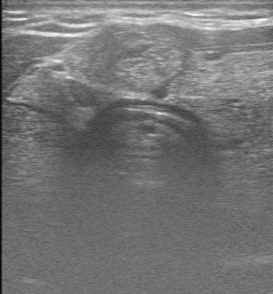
Still image from a thyroid ultrasound examination.
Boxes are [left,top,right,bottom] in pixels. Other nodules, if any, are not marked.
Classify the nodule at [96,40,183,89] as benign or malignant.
Benign.